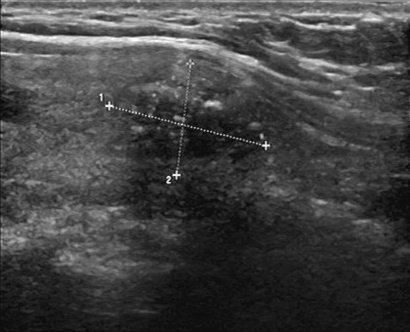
Thyroid sonogram, B-mode.
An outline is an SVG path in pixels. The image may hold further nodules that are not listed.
Finding: The nodule is at M108 96L109 114L123 144L142 163L168 174L188 176L257 164L274 146L213 76L186 64L171 63L135 74Z.
Biopsy outcome: malignant.